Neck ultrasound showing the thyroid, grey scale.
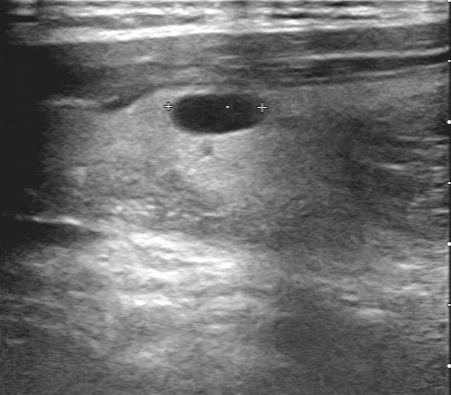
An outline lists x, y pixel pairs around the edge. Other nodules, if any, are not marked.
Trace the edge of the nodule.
[170, 114, 170, 121, 184, 135, 211, 135, 253, 127, 261, 118, 255, 98, 236, 92, 192, 92, 182, 96, 173, 103]
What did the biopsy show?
It was benign on biopsy.